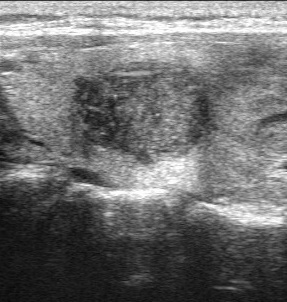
Grey-scale thyroid ultrasound image.
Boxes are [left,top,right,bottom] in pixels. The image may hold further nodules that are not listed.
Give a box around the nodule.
[53,56,225,170]
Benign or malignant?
Needle biopsy: malignant.